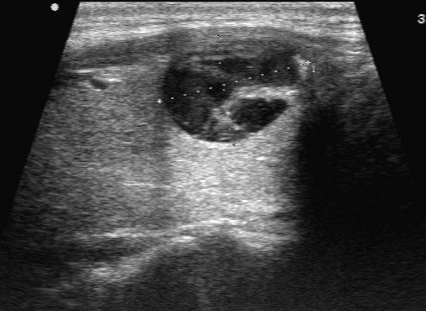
B-mode ultrasound of the thyroid.
Calipers are visible.
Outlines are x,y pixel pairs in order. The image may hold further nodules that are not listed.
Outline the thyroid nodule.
[185,44,163,67,155,94,165,113,190,134,223,141,244,140,284,115,304,91,309,76,306,63,297,51,277,41,214,37]
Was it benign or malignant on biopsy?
Benign.